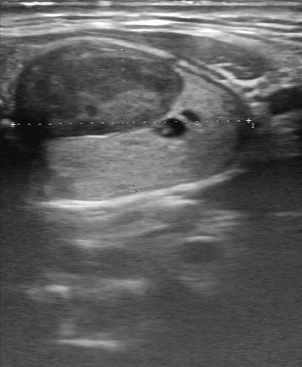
Neck ultrasound showing the thyroid, grey scale.
Calipers have been placed.
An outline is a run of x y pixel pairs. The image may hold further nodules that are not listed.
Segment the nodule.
8 86 14 136 28 148 47 154 142 134 162 124 182 106 186 76 174 61 100 39 39 38
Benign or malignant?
Benign.